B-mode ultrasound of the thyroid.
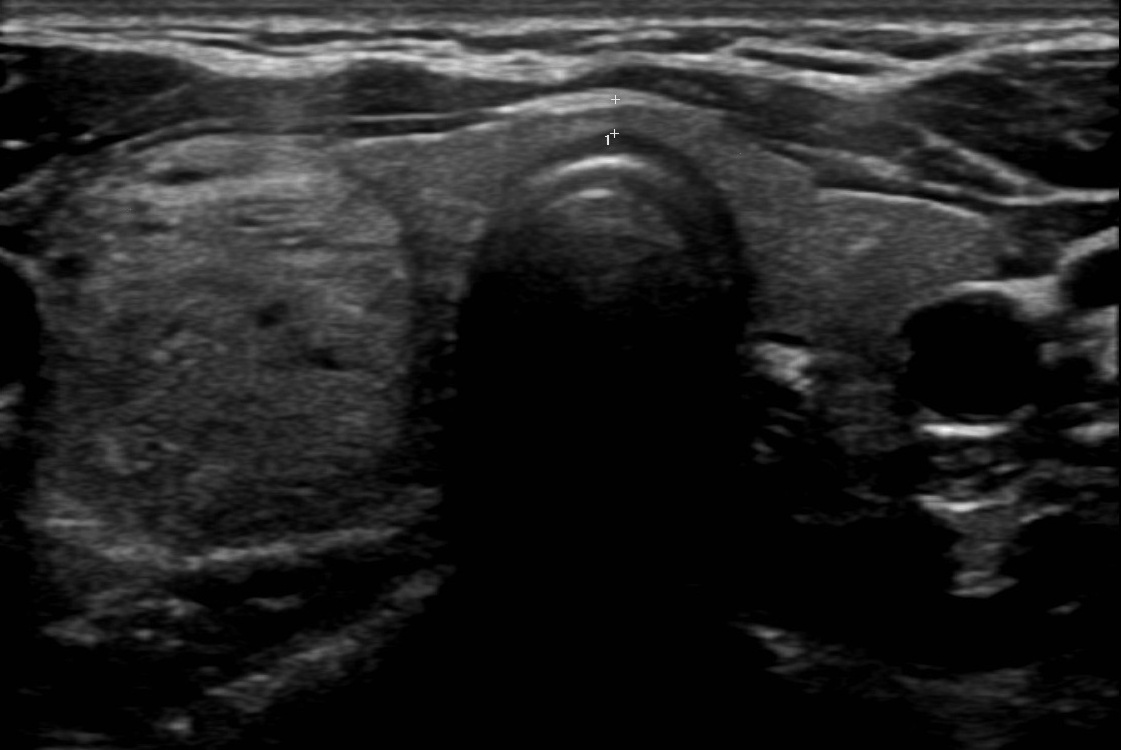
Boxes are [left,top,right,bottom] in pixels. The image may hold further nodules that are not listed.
A thyroid nodule, benign on biopsy, at [2,134,433,561]. Its width is about two fifths of the image's.